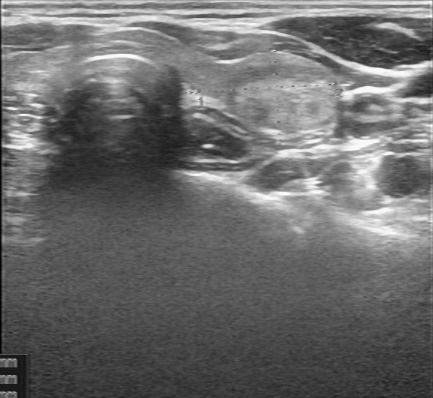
B-mode ultrasound of the thyroid.
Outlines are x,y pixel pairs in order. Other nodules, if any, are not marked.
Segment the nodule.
[226,91,229,110,236,121,250,134,266,141,294,146,318,141,331,133,338,114,339,87,335,76,329,68,314,62,290,59,260,60,243,69]
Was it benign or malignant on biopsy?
Cytology from needle biopsy was benign.